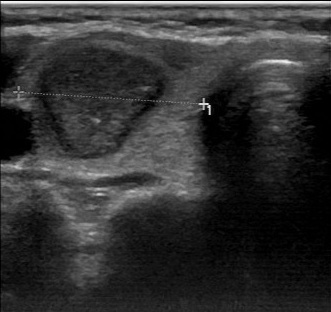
Thyroid sonogram, B-mode.
The image carries calipers.
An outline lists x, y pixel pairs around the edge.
Finding: Thyroid nodule: [168, 66, 128, 47, 102, 40, 84, 41, 56, 50, 39, 61, 32, 73, 30, 92, 44, 120, 68, 148, 89, 155, 108, 154, 164, 101, 172, 81].
Biopsy outcome: malignant.